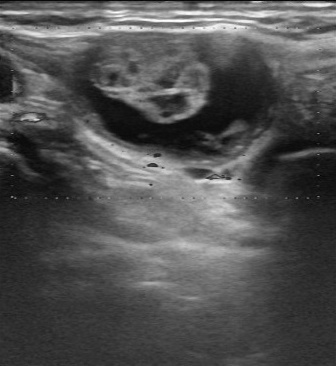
B-mode ultrasound of the thyroid.
Calipers have been placed.
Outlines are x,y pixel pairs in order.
There is a thyroid nodule at [73,57,65,76,70,91,96,118,106,138,134,151,214,164,245,153,265,135,271,121,274,84,257,51,246,41,101,43]. Needle biopsy: benign.